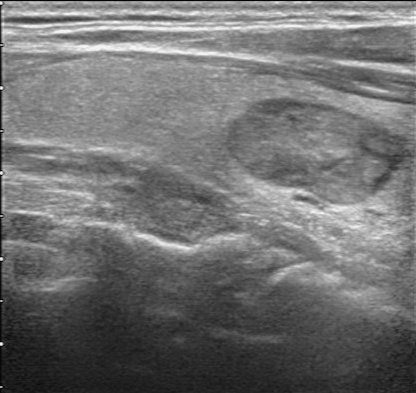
B-mode ultrasound of the thyroid.
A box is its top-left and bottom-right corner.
Biopsy-proven benign nodule at (227, 100), (406, 204). It spans about two fifths of the image width.